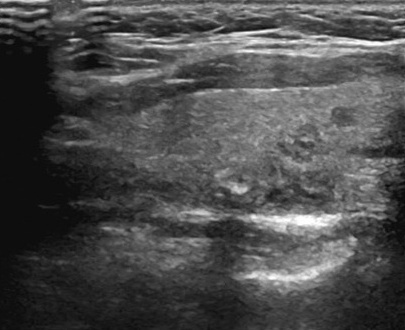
Thyroid sonogram, B-mode.
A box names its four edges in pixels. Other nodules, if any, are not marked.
Nodule: left=217, top=131, right=340, bottom=214
Biopsy result: benign